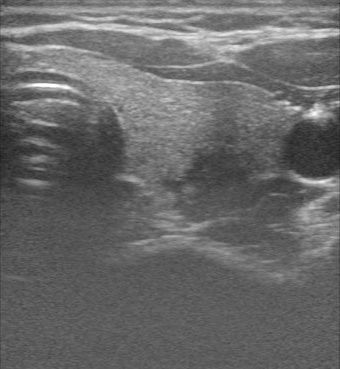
B-mode ultrasound of the thyroid.
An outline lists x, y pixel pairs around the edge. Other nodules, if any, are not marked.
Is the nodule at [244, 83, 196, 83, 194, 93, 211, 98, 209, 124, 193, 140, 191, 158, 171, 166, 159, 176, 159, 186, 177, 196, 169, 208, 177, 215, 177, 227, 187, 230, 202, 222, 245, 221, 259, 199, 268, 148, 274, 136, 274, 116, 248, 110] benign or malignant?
Cytology from needle biopsy was malignant.